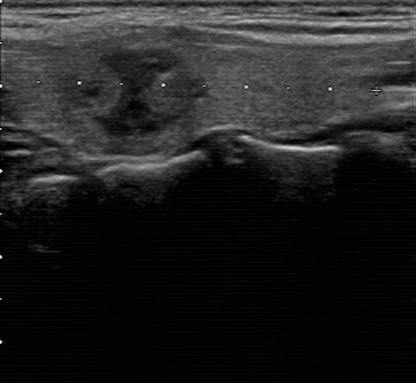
B-mode thyroid ultrasound.
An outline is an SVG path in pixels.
Thyroid nodule: M181 52L167 45L125 44L91 49L65 62L51 79L47 92L49 108L59 130L77 147L90 153L144 155L157 152L197 111L202 91L196 73Z. Benign on needle biopsy.